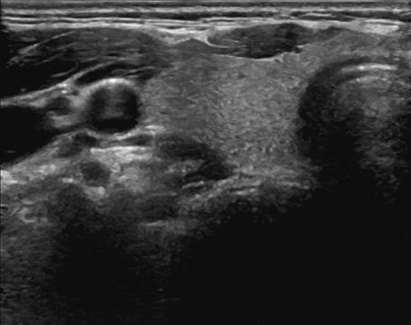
B-mode thyroid ultrasound.
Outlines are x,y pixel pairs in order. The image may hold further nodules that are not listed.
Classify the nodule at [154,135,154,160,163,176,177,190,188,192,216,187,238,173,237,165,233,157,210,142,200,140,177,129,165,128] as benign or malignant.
Malignant.